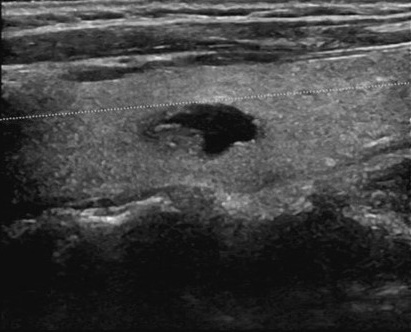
Still image from a thyroid ultrasound examination.
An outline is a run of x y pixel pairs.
Finding: A nodule is marked at 132 118 134 139 150 148 152 158 207 165 238 148 251 148 262 139 268 119 248 114 235 104 211 101 176 102. It spans about a third of the image width.
Biopsy outcome: benign.